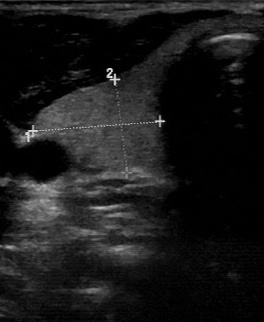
Still image from a thyroid ultrasound examination.
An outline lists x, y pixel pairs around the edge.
Findings: Thyroid nodule: [73, 154, 70, 166, 71, 171, 78, 175, 87, 177, 104, 176, 106, 161, 98, 153, 92, 150, 81, 150]. Its width is about an eighth of the image's.
Recorded diagnosis: benign.